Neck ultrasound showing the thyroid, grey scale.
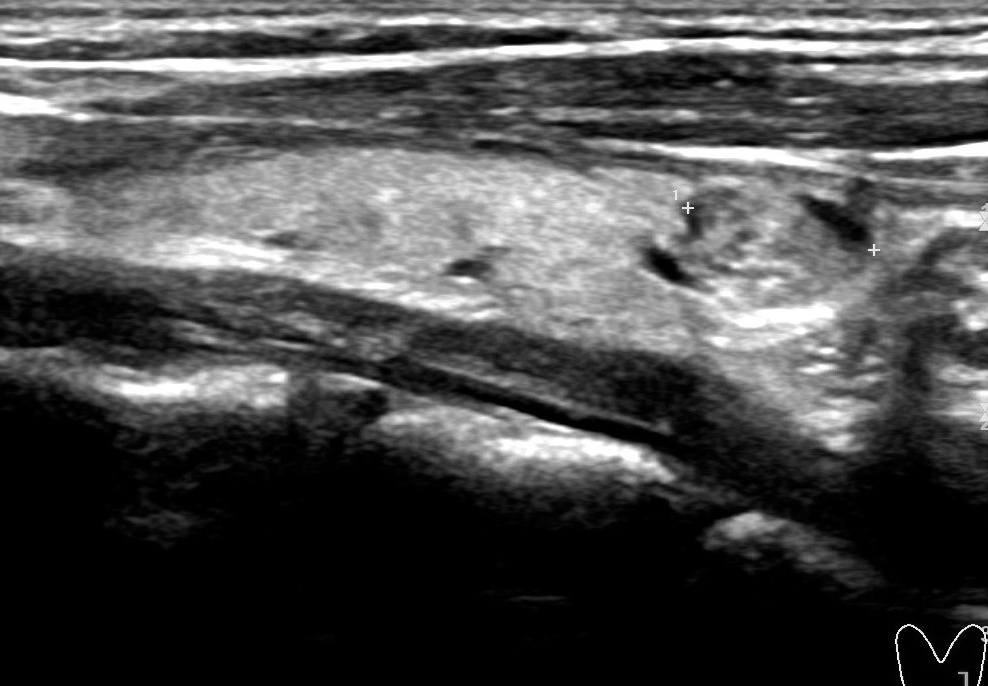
Calipers are visible.
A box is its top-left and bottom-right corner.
Benign nodule (needle biopsy): (634, 187), (873, 307).